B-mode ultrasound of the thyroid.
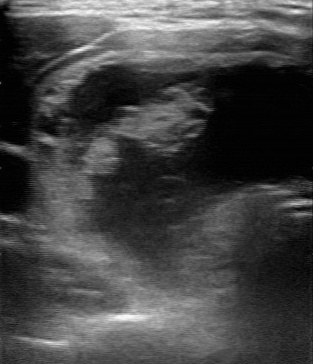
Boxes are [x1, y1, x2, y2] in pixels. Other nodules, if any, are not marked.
Findings: A focal thyroid nodule is seen at [33, 47, 313, 299].
Cytology: benign.